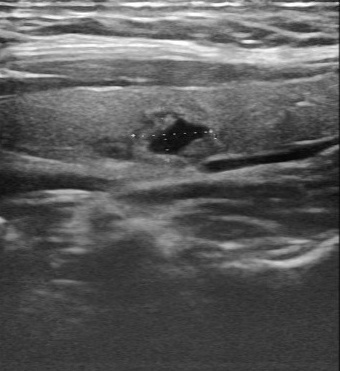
Grey-scale thyroid ultrasound image.
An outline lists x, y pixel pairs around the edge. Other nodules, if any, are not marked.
{"nodules": [{"outline": [230, 142, 195, 99, 175, 96, 143, 107, 127, 126, 88, 141, 85, 153, 92, 158, 180, 169, 225, 151, 230, 147]}], "biopsy": "benign"}